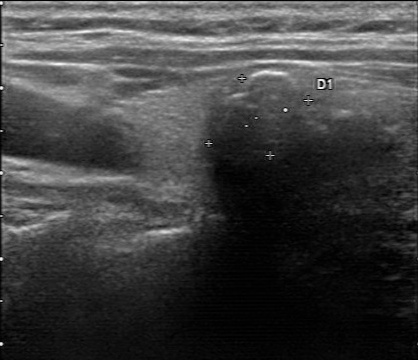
B-mode ultrasound of the thyroid.
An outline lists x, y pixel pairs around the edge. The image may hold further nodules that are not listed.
{"nodules": [{"outline": [209, 96, 206, 125, 211, 144, 222, 156, 280, 158, 302, 147, 312, 129, 313, 107, 309, 91, 290, 78, 268, 74, 235, 75, 219, 83]}], "biopsy": "benign"}